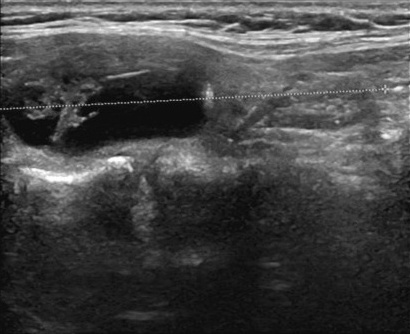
B-mode thyroid ultrasound.
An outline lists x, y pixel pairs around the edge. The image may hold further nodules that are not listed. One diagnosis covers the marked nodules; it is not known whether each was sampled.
{"nodules": [{"outline": [210, 99, 185, 64, 122, 50, 71, 52, 31, 68, 4, 90, 0, 125, 10, 141, 23, 148, 70, 159, 104, 145, 188, 136, 205, 128, 211, 116]}, {"outline": [381, 83, 354, 71, 328, 70, 313, 73, 297, 82, 266, 111, 270, 126, 284, 133, 343, 131, 361, 122, 378, 107, 382, 97]}], "recorded_diagnosis": "benign"}